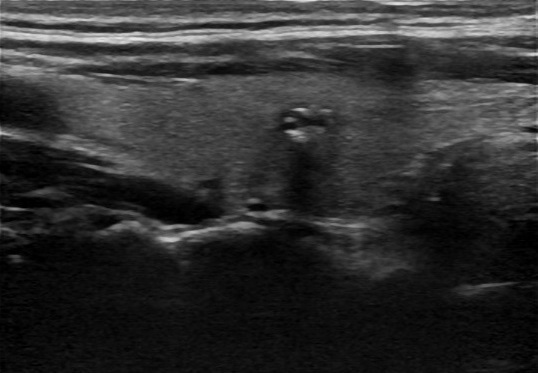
Neck ultrasound showing the thyroid, grey scale.
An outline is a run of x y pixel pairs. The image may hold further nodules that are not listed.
Thyroid nodule: 342 112 329 100 294 100 284 105 279 112 279 126 283 134 296 143 325 142 334 139 342 131. Biopsy result: malignant.